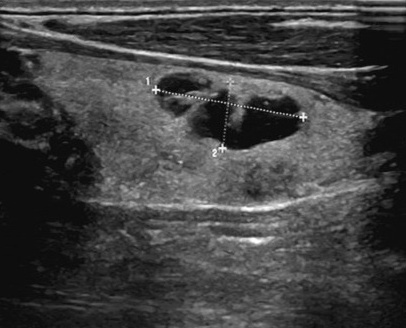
Still image from a thyroid ultrasound examination.
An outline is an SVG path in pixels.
Biopsy-proven benign nodule at M153 81L156 105L180 138L207 150L240 152L289 141L307 129L308 115L300 101L279 88L201 71L168 70Z.